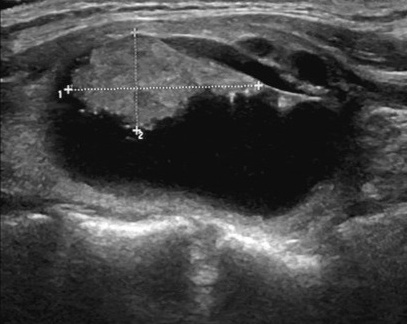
B-mode ultrasound of the thyroid.
The image carries calipers.
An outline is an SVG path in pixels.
A thyroid nodule, benign on biopsy, at M42 89L41 133L49 157L67 176L94 188L191 199L258 216L284 214L333 179L350 112L337 93L203 36L132 32L95 40L61 57Z.